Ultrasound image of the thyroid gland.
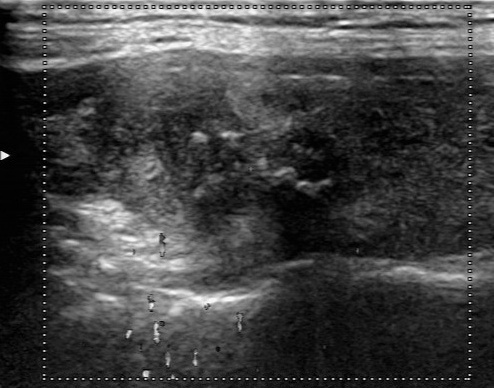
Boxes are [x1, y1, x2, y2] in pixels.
A focal thyroid nodule is seen at [15, 61, 494, 294]. It was benign on biopsy.